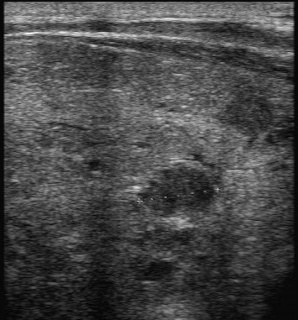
B-mode ultrasound of the thyroid.
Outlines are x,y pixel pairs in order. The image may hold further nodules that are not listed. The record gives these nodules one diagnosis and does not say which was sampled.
Finding: There are two marked nodules (left to right): [213,184,205,171,199,168,182,165,159,173,143,185,140,191,139,204,144,214,171,216,182,213,194,213,209,207,213,197]; [227,109,225,115,225,125,232,131,245,136,257,136,264,133,268,125,269,113,268,108,261,101,254,98,242,98].
Diagnosis on record: benign, recorded for the image as a whole.